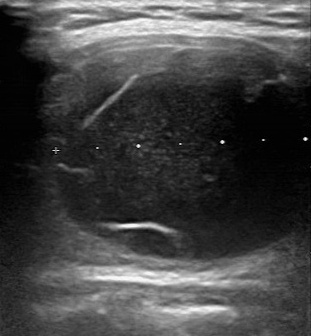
Thyroid sonogram, B-mode.
Calipers have been placed.
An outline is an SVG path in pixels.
There is a thyroid nodule at M67 120L58 150L59 198L66 215L100 242L203 265L268 249L311 212V87L296 74L215 64L141 66L95 87Z. Needle biopsy: benign.